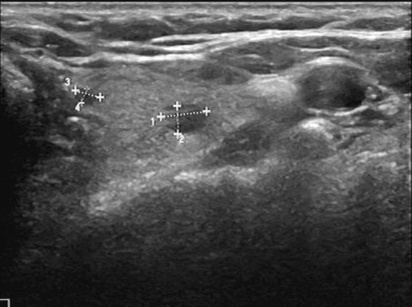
Neck ultrasound showing the thyroid, grey scale.
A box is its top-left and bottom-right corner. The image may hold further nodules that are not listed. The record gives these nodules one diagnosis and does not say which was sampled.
There are two marked nodules (left to right): (74, 85), (97, 107); (161, 103), (209, 135). The diagnosis recorded for this image is benign.